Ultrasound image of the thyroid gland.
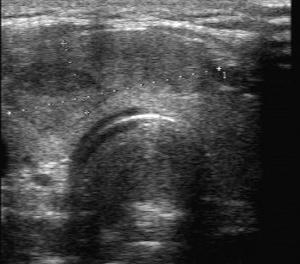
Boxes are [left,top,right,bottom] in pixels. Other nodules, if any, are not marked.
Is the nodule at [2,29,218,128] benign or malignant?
Cytology from needle biopsy was benign.